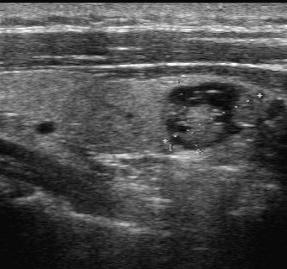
Grey-scale thyroid ultrasound image.
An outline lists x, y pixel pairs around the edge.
A focal thyroid nodule is seen at [163, 99, 162, 128, 165, 143, 188, 156, 233, 144, 263, 128, 270, 118, 273, 105, 266, 92, 224, 79, 193, 79, 169, 85]. Benign on needle biopsy.